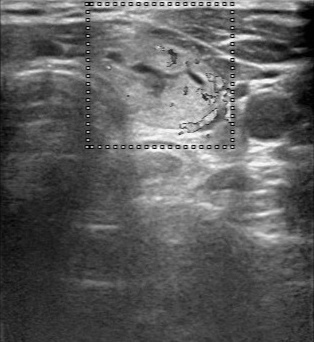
Thyroid ultrasound.
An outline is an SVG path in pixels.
nodule: M87 40L93 59L118 91L122 116L136 124L177 135L197 134L212 128L229 109L227 85L211 63L198 52L174 43L148 22L124 19L101 24Z
biopsy: malignant